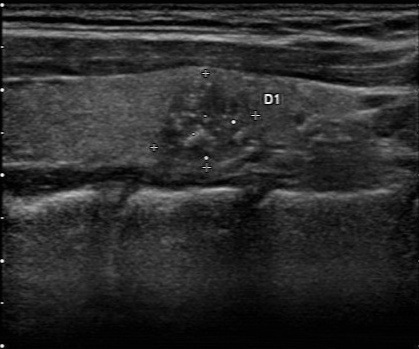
Thyroid sonogram, B-mode.
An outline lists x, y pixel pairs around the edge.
Malignant nodule (needle biopsy): [153, 140, 153, 167, 186, 166, 220, 173, 236, 172, 246, 162, 265, 166, 287, 154, 290, 143, 278, 144, 267, 136, 272, 127, 264, 122, 262, 94, 254, 77, 213, 68, 192, 75, 174, 90, 158, 119]. It spans about a third of the image width.